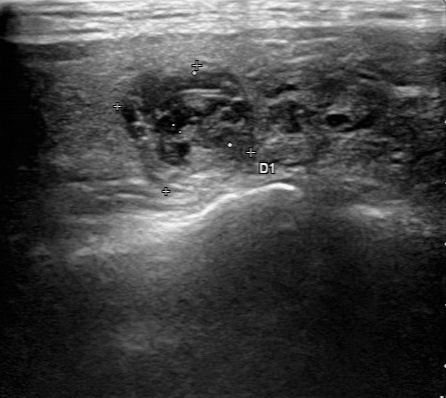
Still image from a thyroid ultrasound examination.
Calipers are visible.
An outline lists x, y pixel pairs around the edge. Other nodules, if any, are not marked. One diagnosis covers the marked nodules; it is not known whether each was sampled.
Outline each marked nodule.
A lobed area that may be several touching nodules is marked at [119, 101, 118, 116, 140, 165, 171, 193, 200, 192, 229, 175, 281, 165, 428, 193, 446, 181, 446, 74, 396, 85, 363, 70, 256, 79, 201, 67, 140, 77].
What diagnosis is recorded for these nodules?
One diagnosis is recorded for this image: benign.